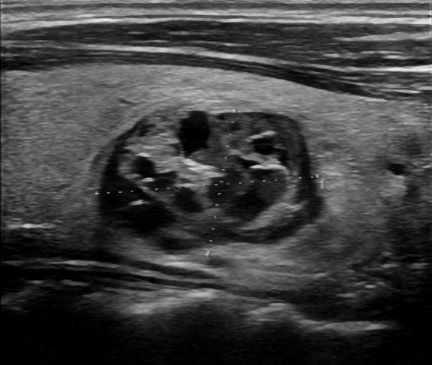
Neck ultrasound showing the thyroid, grey scale.
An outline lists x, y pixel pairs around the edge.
The nodule is at [98, 167, 95, 204, 114, 228, 163, 251, 289, 242, 308, 230, 319, 207, 312, 153, 298, 123, 267, 112, 156, 111, 129, 125]. Benign on needle biopsy.